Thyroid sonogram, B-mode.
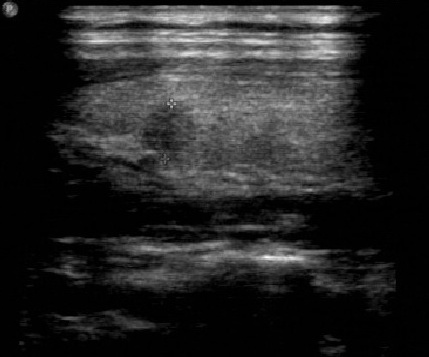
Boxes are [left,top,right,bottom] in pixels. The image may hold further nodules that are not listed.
Ultrasound: A nodule is marked at [143,102,202,162].
Biopsy: malignant.